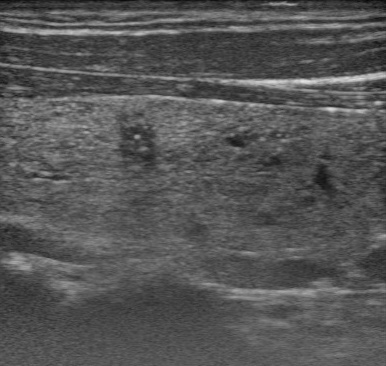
Still image from a thyroid ultrasound examination.
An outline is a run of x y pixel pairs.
Location: 120 111 114 114 116 141 112 149 120 165 122 174 133 178 146 179 156 171 163 159 159 140 159 128 150 115 142 109
Cytology: malignant